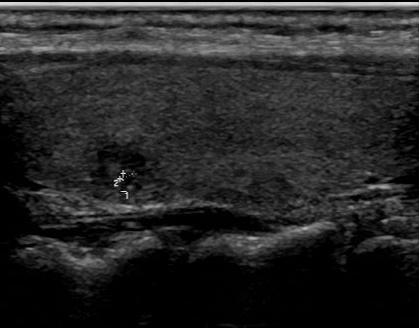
B-mode ultrasound of the thyroid.
The image carries calipers.
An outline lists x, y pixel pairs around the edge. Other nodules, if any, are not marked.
Benign nodule (needle biopsy): [94, 148, 87, 162, 87, 183, 102, 198, 133, 204, 147, 202, 162, 195, 169, 180, 160, 160, 150, 149, 140, 145, 124, 143, 104, 143]. It spans about a fifth of the image width.